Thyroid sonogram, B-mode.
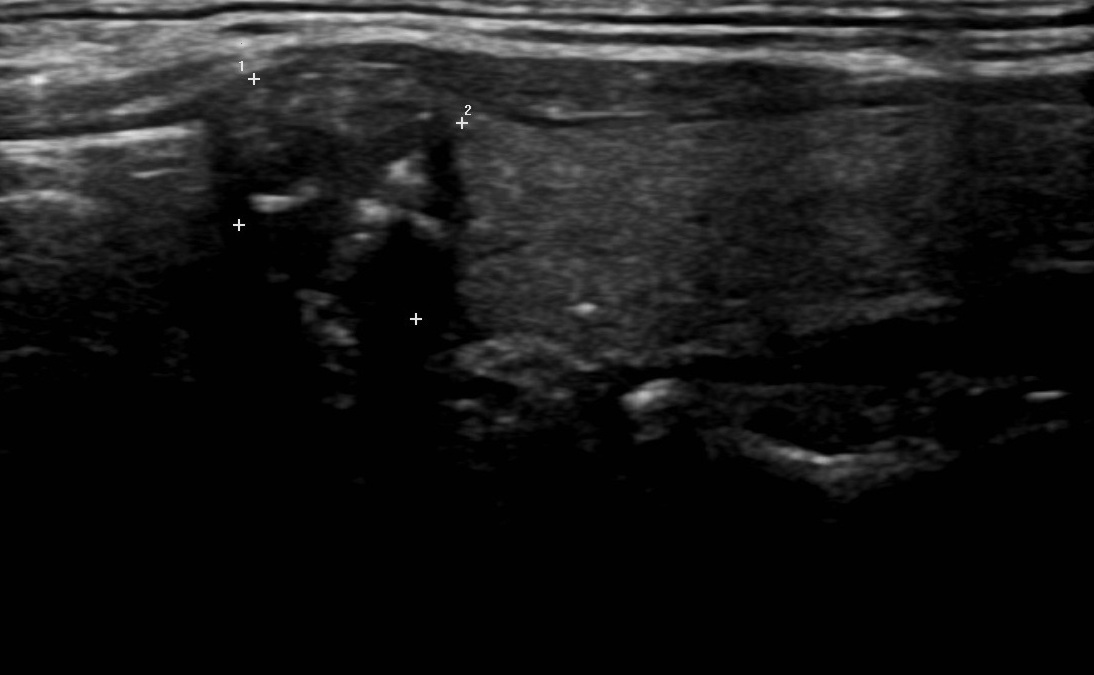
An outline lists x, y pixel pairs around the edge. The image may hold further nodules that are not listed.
A nodule is marked at [470, 100, 385, 58, 300, 54, 217, 85, 195, 115, 214, 195, 184, 215, 179, 250, 150, 282, 175, 392, 227, 420, 324, 421, 401, 408, 455, 371, 458, 347, 491, 339, 487, 306, 465, 295, 470, 269, 526, 241, 476, 221, 459, 158]. Malignant on needle biopsy.